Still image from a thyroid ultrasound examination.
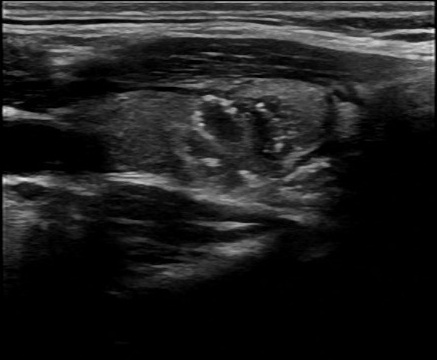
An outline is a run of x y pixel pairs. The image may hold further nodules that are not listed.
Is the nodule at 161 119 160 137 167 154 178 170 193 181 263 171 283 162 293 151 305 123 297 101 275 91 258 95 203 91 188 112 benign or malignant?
Malignant.